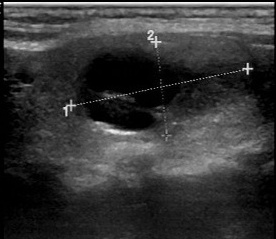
B-mode ultrasound of the thyroid.
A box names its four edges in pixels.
The nodule is at left=58, top=33, right=246, bottom=134. Its width is about two thirds of the image's. Benign on needle biopsy.